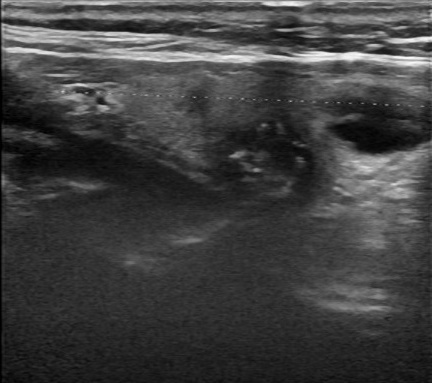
B-mode thyroid ultrasound.
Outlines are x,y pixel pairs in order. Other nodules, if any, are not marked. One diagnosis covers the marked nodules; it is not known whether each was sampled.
nodule 1: [223,136,213,155,212,171,215,182,227,193,243,201,274,207,296,204,312,195,319,182,320,159,314,145,297,128,287,123,269,121,242,126]
nodule 2: [323,101,321,119,326,130,345,146,363,153,411,152,428,142,432,134,432,105,425,95,411,87,387,84,350,86,333,90]
diagnosis: malignant (for the image as a whole)